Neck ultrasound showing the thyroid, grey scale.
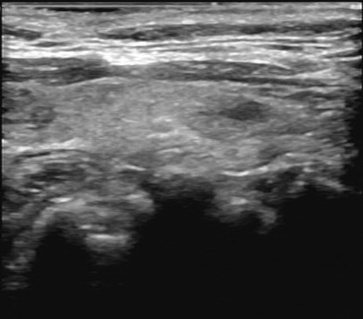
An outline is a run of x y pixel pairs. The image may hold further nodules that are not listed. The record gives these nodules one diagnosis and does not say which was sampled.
Finding: There are two marked nodules (left to right): 2 111 3 138 29 141 69 142 86 120 75 99 64 97 33 96; 186 128 220 147 245 141 276 124 279 106 258 96 218 95 191 107.
Diagnosis on record: benign, recorded for the image as a whole.